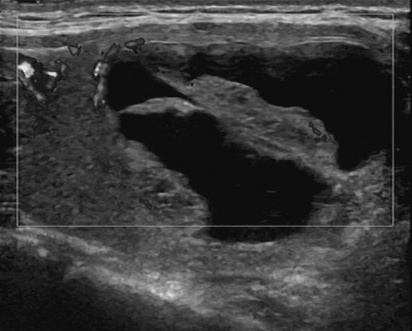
Ultrasound image of the thyroid gland.
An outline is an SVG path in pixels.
Finding: There is a thyroid nodule at M407 92L383 59L345 38L138 41L103 54L91 74L109 148L130 179L199 235L244 242L332 229L389 194L407 149Z. Its width is about three quarters of the image's.
Biopsy outcome: benign.